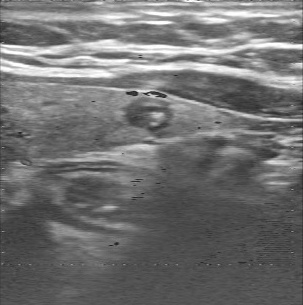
Still image from a thyroid ultrasound examination.
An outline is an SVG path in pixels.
A focal thyroid nodule is seen at M121 104L119 117L122 123L128 128L148 136L162 137L171 129L175 120V105L173 101L169 98L156 93L141 91L136 93Z. Its width is about a fifth of the image's. Needle biopsy: benign.